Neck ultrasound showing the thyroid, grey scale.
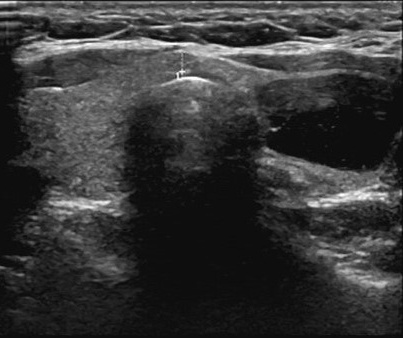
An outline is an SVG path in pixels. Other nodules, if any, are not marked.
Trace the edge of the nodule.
M256 85L259 141L280 155L343 173L359 174L377 169L389 157L400 127L402 86L345 72L275 78Z
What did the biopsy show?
Benign.